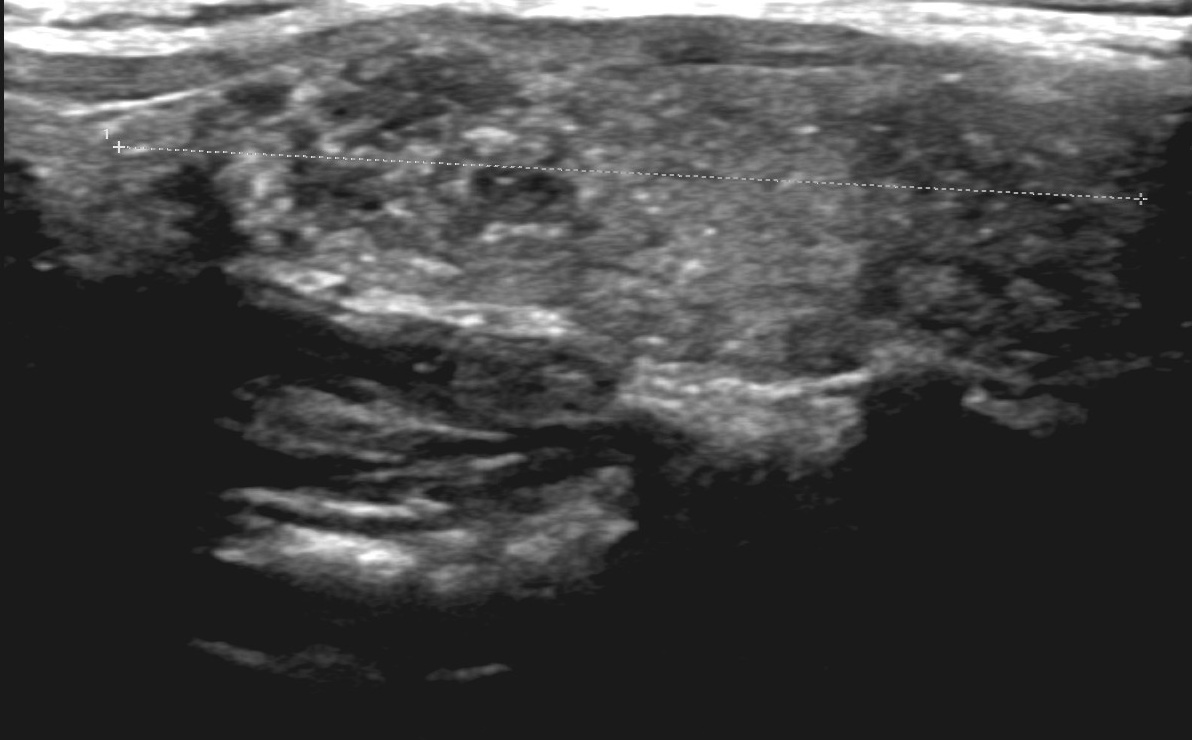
Thyroid sonogram, B-mode.
The image carries calipers.
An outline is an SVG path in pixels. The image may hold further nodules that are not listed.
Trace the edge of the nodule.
M207 123L205 167L221 212L248 239L345 278L510 302L565 292L594 258L599 199L585 143L539 87L479 51L411 41L318 48L248 74Z
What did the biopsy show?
Biopsy result: malignant.